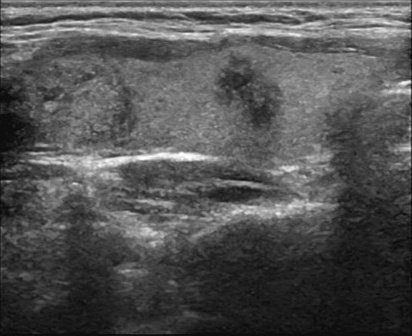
Neck ultrasound showing the thyroid, grey scale.
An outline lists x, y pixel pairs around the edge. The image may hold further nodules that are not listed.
{"nodules": [{"outline": [233, 46, 223, 64, 223, 74, 212, 84, 212, 93, 226, 102, 241, 103, 245, 112, 246, 123, 257, 131, 275, 126, 285, 106, 284, 99, 275, 80, 259, 71, 252, 57]}], "biopsy": "malignant"}